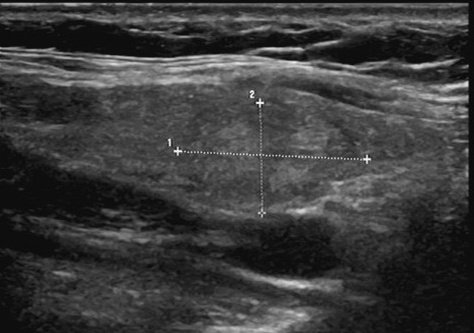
Still image from a thyroid ultrasound examination.
Calipers are visible.
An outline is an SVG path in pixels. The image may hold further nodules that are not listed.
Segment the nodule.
M174 149L179 184L198 200L237 213L277 212L321 201L355 182L365 165L351 124L318 105L277 94L217 99L188 124Z
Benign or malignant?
Cytology from needle biopsy was benign.